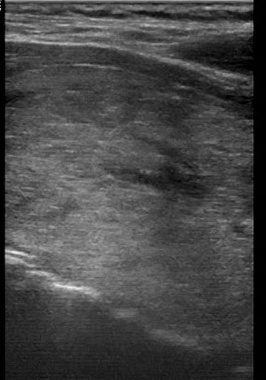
Still image from a thyroid ultrasound examination.
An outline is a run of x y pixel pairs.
Findings: A nodule is marked at 88 151 92 174 100 191 138 209 181 211 205 203 210 194 208 177 197 161 149 138 107 132 95 140. Its width is about half of the image's.
Cytology: benign.